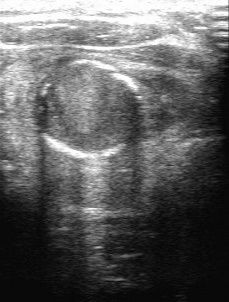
Neck ultrasound showing the thyroid, grey scale.
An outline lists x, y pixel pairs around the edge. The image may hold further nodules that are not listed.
{"nodules": [{"outline": [38, 77, 30, 106, 29, 124, 30, 130, 46, 148, 72, 160, 99, 162, 116, 157, 130, 145, 145, 138, 146, 100, 142, 85, 116, 60, 90, 54, 56, 56]}], "biopsy": "malignant"}